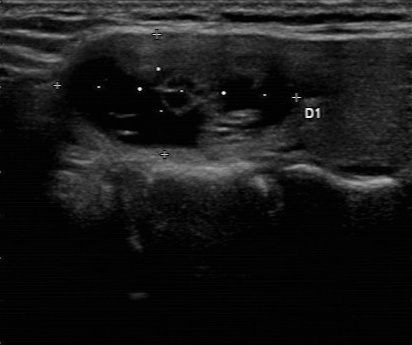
Neck ultrasound showing the thyroid, grey scale.
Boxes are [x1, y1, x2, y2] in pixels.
Benign nodule (needle biopsy): [60, 30, 349, 150].